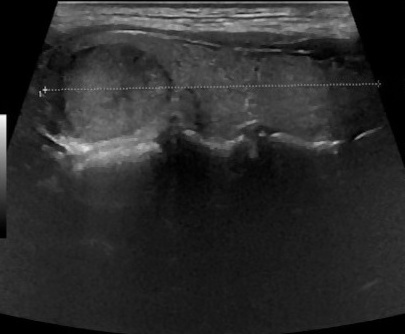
Thyroid sonogram, B-mode.
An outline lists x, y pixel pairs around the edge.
Location: [43, 78, 41, 111, 44, 123, 52, 133, 71, 139, 100, 140, 136, 131, 165, 108, 172, 88, 168, 73, 152, 56, 128, 46, 86, 45, 72, 49, 58, 57, 48, 67]
Cytology: benign